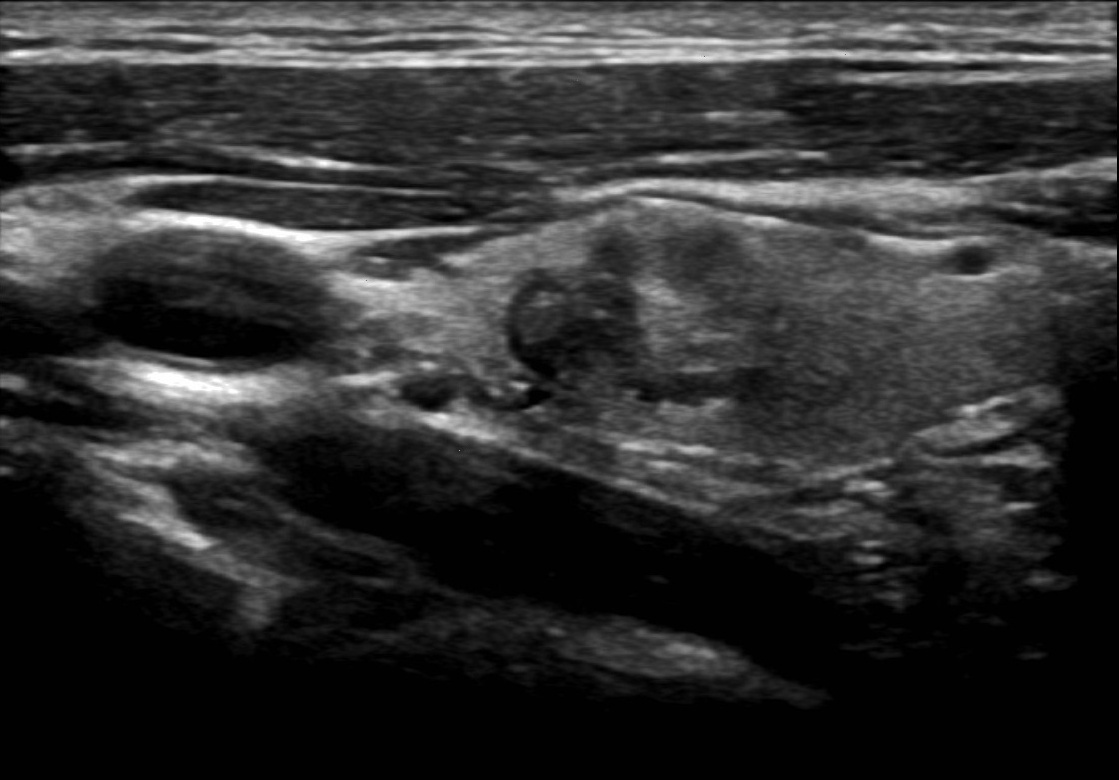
Grey-scale thyroid ultrasound image.
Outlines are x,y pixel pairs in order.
A nodule is marked at [397,395,539,455,726,508,857,470,1021,387,969,352,862,228,698,206,578,228,578,256,507,272,465,340,419,355]. Its width is about three fifths of the image's. Needle biopsy: benign.